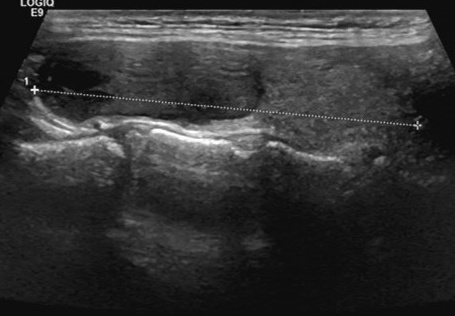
Grey-scale thyroid ultrasound image.
Calipers are visible.
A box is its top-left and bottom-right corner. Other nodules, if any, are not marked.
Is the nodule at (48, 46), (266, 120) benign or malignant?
Cytology from needle biopsy was benign.